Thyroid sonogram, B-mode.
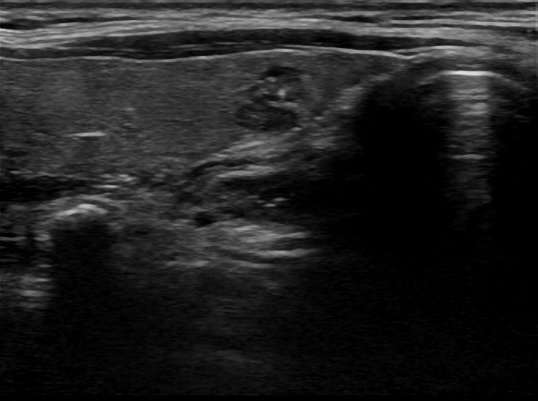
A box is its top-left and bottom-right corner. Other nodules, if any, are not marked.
Nodule: (227, 62), (312, 137)
Biopsy result: malignant